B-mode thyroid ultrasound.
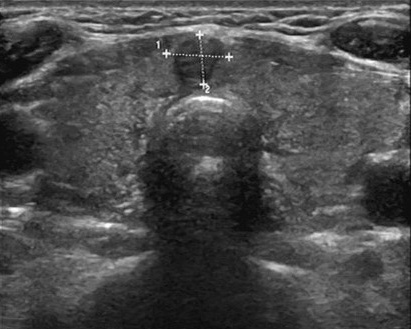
Calipers have been placed.
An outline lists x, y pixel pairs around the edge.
Ultrasound: Thyroid nodule: [221, 37, 210, 37, 201, 32, 182, 41, 175, 48, 173, 58, 173, 71, 184, 88, 195, 92, 208, 83, 227, 52, 228, 43].
Biopsy: malignant.